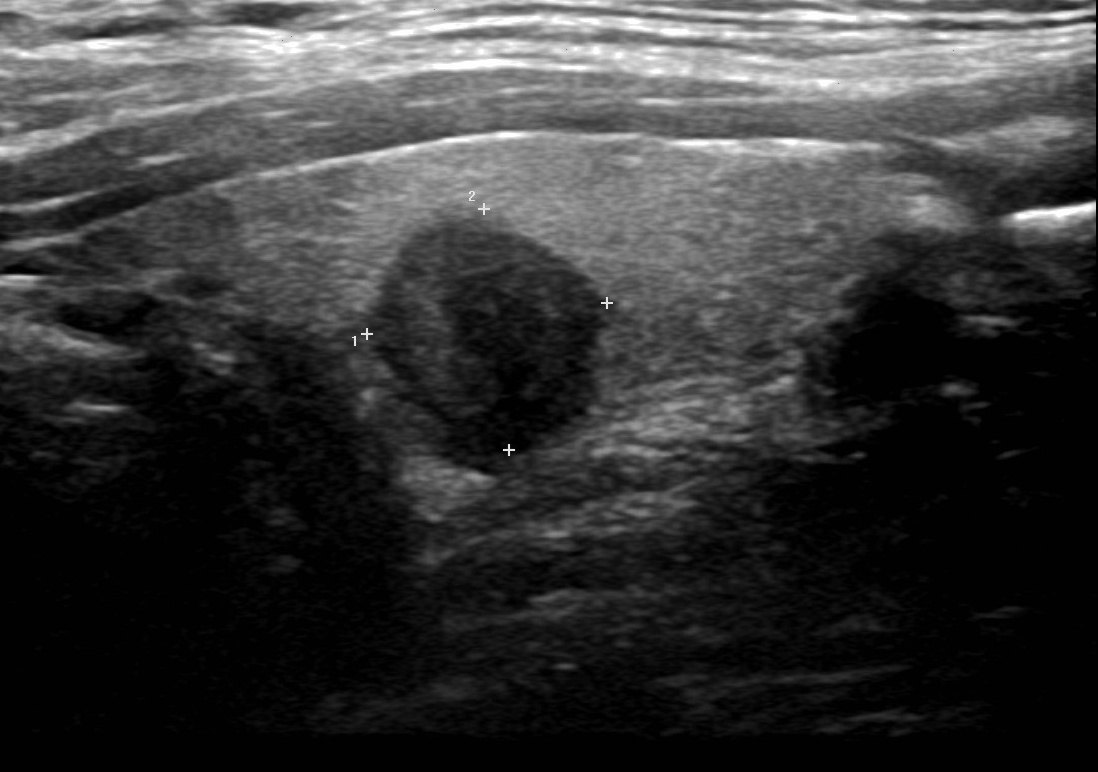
B-mode thyroid ultrasound.
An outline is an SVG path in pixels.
nodule: M461 202L432 210L392 243L368 296L363 337L389 403L436 464L508 475L559 454L586 425L609 365L614 299L599 269L552 230L497 204Z
biopsy: malignant